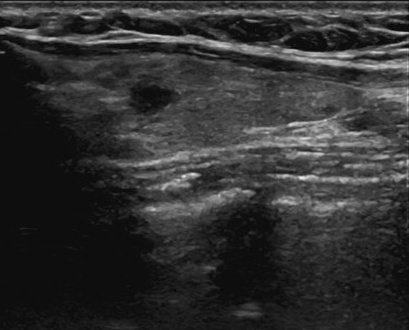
Grey-scale thyroid ultrasound image.
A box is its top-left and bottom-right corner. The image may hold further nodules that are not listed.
Malignant nodule (needle biopsy): (126, 72), (183, 117).